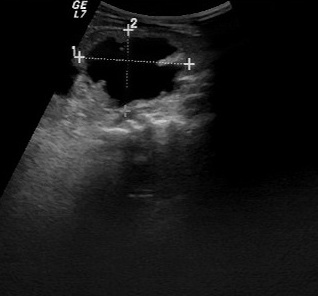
B-mode thyroid ultrasound.
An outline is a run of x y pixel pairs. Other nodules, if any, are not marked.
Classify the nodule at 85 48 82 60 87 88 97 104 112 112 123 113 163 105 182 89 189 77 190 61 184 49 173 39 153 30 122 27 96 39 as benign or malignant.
Benign.